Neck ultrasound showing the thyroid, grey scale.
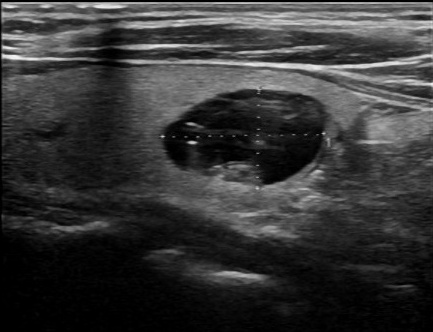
Calipers are visible.
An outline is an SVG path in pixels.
Finding: A nodule is marked at M162 130V142L173 166L228 183L272 186L298 174L314 162L323 148L327 118L322 103L305 93L233 88L183 109Z.
Biopsy outcome: benign.